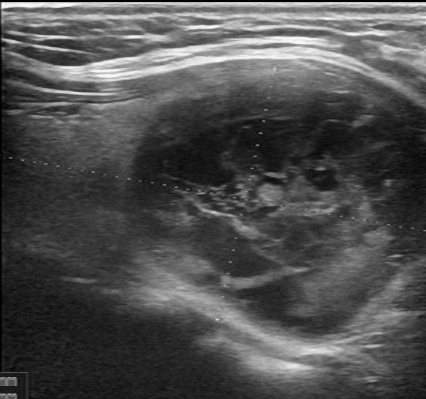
Grey-scale thyroid ultrasound image.
Calipers have been placed.
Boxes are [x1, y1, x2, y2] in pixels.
Biopsy-proven benign nodule at [124, 68, 426, 344].